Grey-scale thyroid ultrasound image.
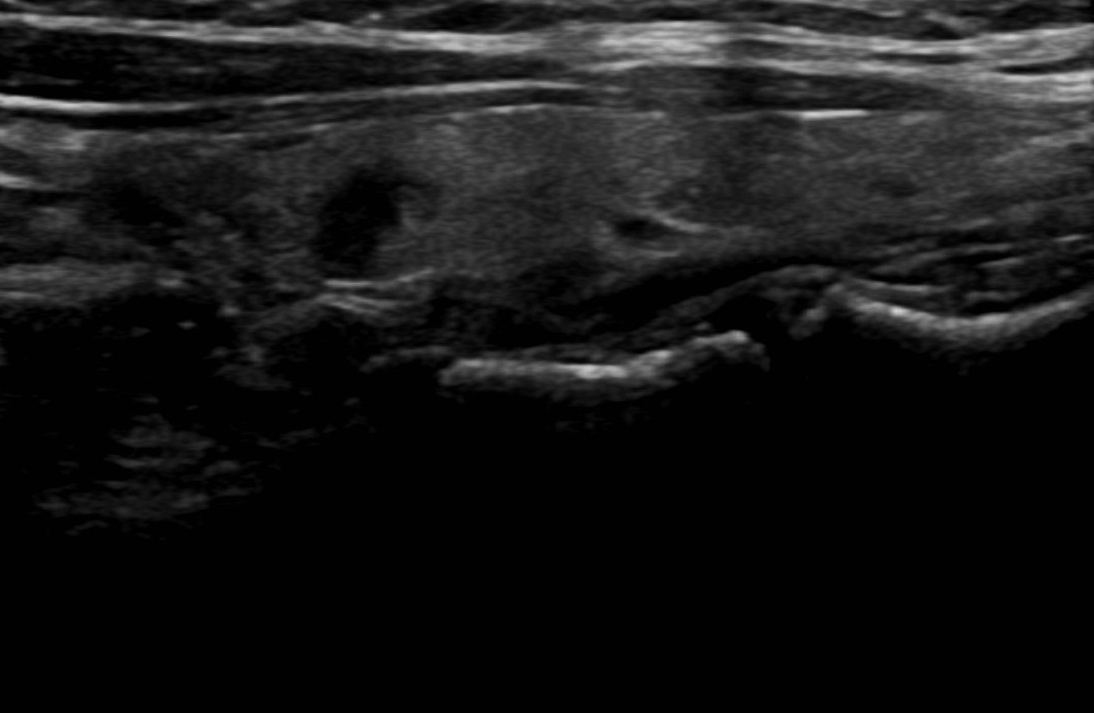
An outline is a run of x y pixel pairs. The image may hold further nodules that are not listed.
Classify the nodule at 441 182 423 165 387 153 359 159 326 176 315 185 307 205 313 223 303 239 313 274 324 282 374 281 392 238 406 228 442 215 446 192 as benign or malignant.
Malignant.